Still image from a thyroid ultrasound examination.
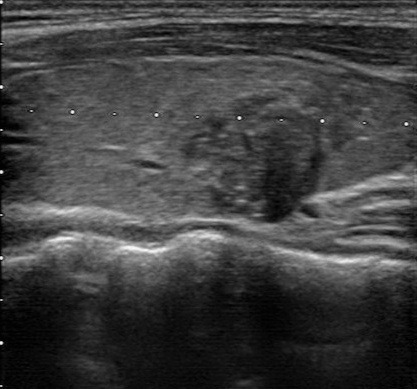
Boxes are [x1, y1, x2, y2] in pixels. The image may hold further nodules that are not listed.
{"nodules": [{"box": [192, 95, 323, 218]}], "biopsy": "malignant"}